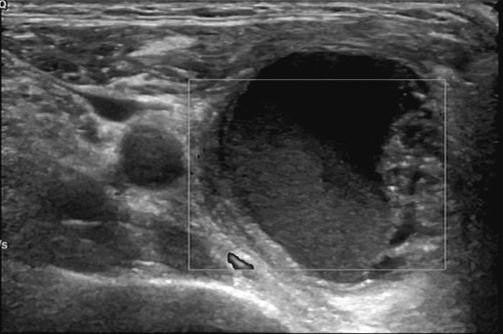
Thyroid ultrasound.
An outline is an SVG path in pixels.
There is a thyroid nodule at M289 51L234 91L210 126L205 164L213 222L286 280L327 295L354 296L443 253L453 215L451 120L438 85L381 57Z. Biopsy result: benign.